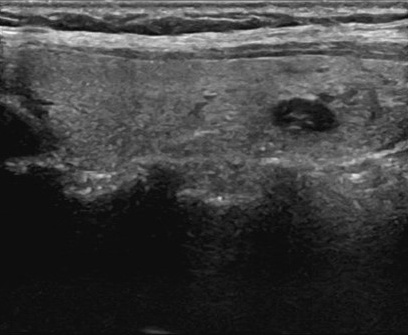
B-mode thyroid ultrasound.
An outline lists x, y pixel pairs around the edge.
Benign nodule (needle biopsy): [269, 117, 271, 126, 278, 128, 284, 137, 289, 138, 311, 137, 318, 132, 329, 132, 342, 126, 337, 114, 321, 101, 298, 94, 278, 101, 271, 109]. Its width is about a sixth of the image's.